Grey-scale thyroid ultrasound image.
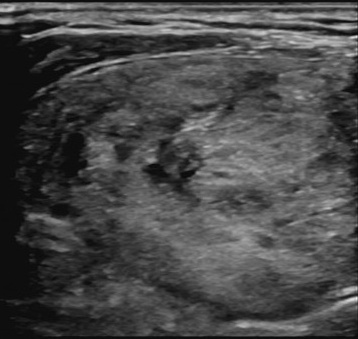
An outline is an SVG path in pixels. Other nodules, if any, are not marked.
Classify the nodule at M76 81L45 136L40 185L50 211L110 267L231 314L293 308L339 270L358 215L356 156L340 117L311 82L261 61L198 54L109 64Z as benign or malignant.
Needle biopsy: benign.